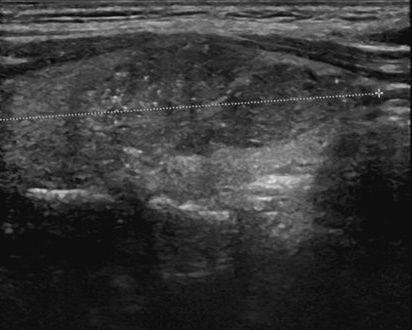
Grey-scale thyroid ultrasound image.
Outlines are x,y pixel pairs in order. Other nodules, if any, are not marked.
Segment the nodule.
[389,96,382,85,342,69,317,74,310,63,274,60,238,40,184,36,144,45,98,76,68,82,56,98,64,117,22,147,14,186,149,202,178,186,177,159,275,151,301,135,321,147,340,121,373,123,385,115]
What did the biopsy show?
Malignant on needle biopsy.